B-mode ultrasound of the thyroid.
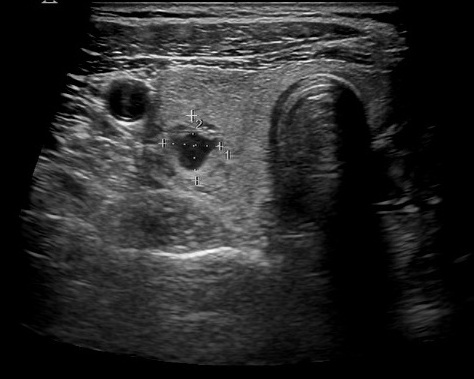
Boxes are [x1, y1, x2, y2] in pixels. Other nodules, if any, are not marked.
{"nodules": [{"box": [162, 116, 221, 175]}], "biopsy": "benign"}